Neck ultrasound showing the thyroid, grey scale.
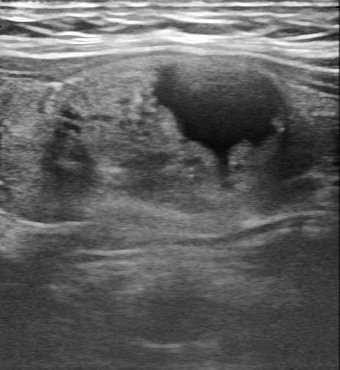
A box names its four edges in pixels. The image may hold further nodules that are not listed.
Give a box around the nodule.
left=28, top=53, right=291, bottom=217
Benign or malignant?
Biopsy result: benign.